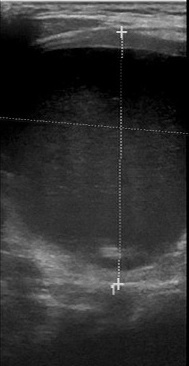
B-mode ultrasound of the thyroid.
The image carries calipers.
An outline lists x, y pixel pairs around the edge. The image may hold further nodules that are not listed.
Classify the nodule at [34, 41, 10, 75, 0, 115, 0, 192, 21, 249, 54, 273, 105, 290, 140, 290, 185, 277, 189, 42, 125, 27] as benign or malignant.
Needle biopsy: benign.